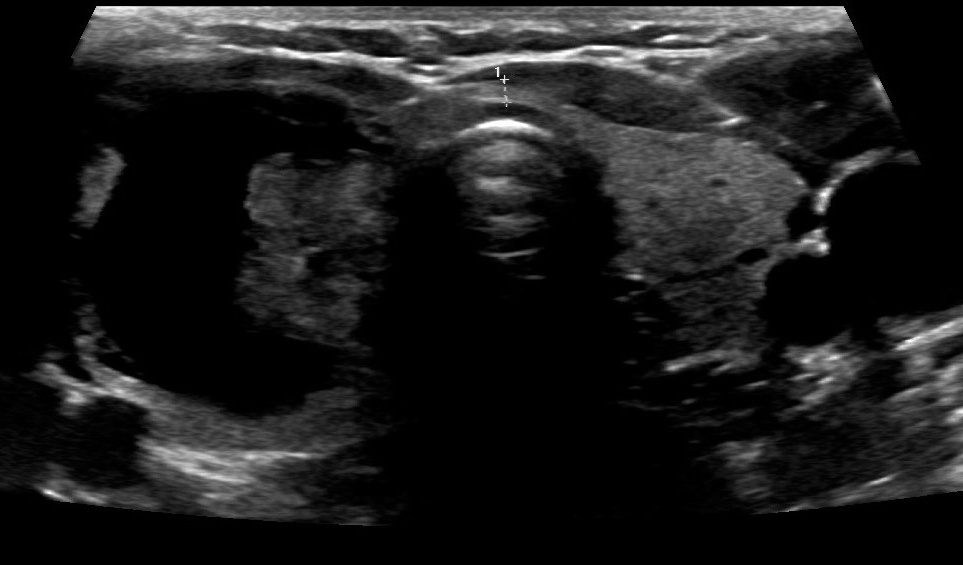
B-mode ultrasound of the thyroid.
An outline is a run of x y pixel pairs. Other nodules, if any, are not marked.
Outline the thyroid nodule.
91 118 69 237 71 313 91 355 227 413 310 413 355 392 362 231 390 132 371 123 168 120 120 107
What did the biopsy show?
Biopsy result: benign.